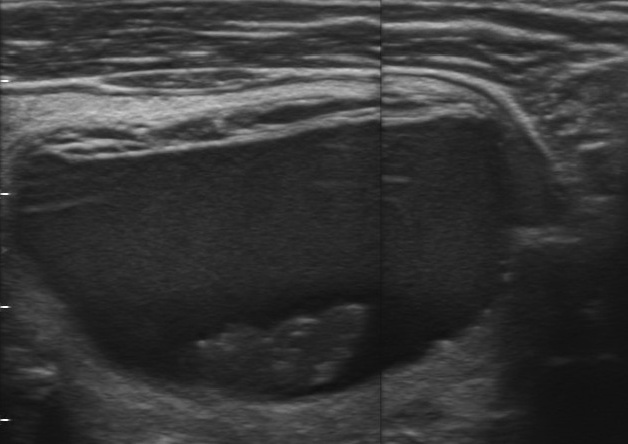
Thyroid sonogram, B-mode.
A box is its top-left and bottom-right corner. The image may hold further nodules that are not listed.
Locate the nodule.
(13, 100), (564, 400)
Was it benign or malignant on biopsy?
Cytology from needle biopsy was benign.